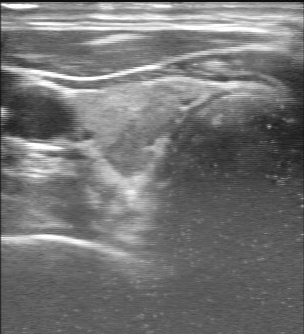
B-mode ultrasound of the thyroid.
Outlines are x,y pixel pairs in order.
A thyroid nodule, malignant on biopsy, at [192,83,181,79,156,79,149,86,142,100,125,114,123,122,114,135,99,146,99,160,110,166,124,181,135,180,152,167,157,155,168,145,185,112,198,96]. Its width is about a third of the image's.